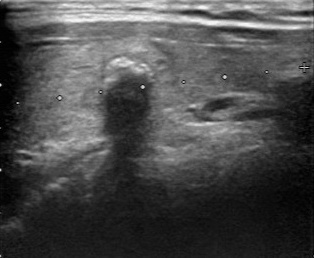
Still image from a thyroid ultrasound examination.
The image carries calipers.
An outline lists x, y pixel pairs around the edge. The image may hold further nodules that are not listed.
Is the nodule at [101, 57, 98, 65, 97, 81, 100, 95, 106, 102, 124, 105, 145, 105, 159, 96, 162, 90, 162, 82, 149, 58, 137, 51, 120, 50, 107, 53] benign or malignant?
Malignant on needle biopsy.